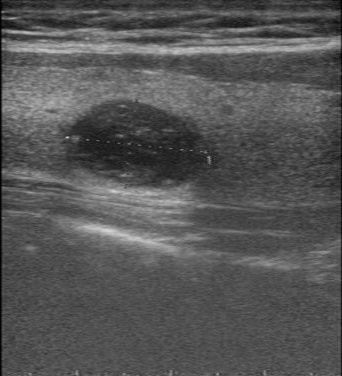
B-mode ultrasound of the thyroid.
The image carries calipers.
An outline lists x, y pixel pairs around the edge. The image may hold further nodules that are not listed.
A thyroid nodule, benign on biopsy, at [65, 132, 69, 165, 86, 174, 127, 187, 165, 187, 198, 174, 207, 157, 204, 140, 187, 121, 141, 102, 119, 102, 90, 108].